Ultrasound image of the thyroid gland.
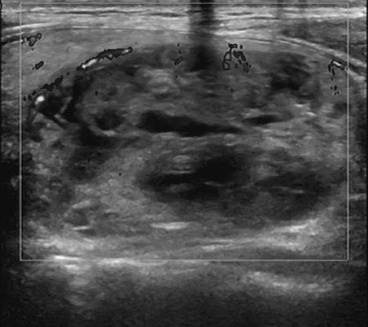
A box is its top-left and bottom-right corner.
Findings: The nodule is at (22, 43), (364, 237).
Cytology: benign.